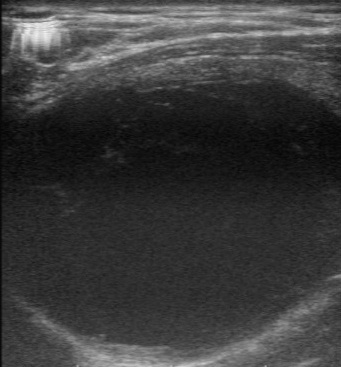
Thyroid sonogram, B-mode.
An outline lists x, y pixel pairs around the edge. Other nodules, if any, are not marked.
{"nodules": [{"outline": [314, 59, 222, 51, 139, 62, 20, 113, 14, 254, 34, 312, 93, 344, 179, 354, 251, 338, 315, 298, 334, 265, 341, 119, 335, 87]}], "biopsy": "benign"}